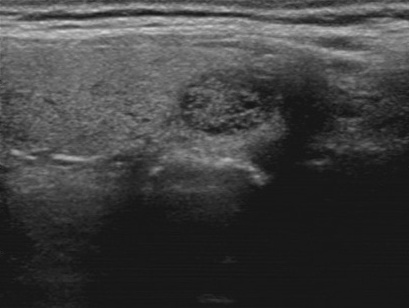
B-mode thyroid ultrasound.
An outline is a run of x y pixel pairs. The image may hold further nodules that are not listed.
nodule: 273 61 253 60 239 67 214 65 195 70 184 80 173 109 161 123 162 131 221 138 254 134 272 122 285 102 278 90 279 73
biopsy: benign